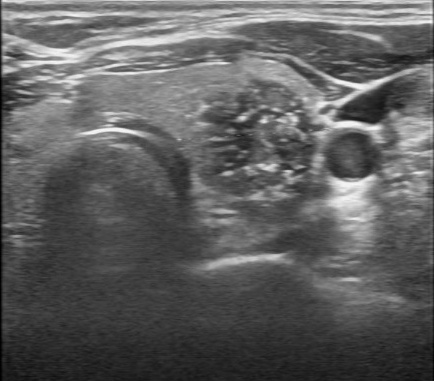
Still image from a thyroid ultrasound examination.
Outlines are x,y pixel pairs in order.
Location: [217,87,203,100,191,127,196,174,219,192,241,202,282,206,299,199,316,167,316,132,308,102,294,88,267,78,249,77]
Cytology: malignant